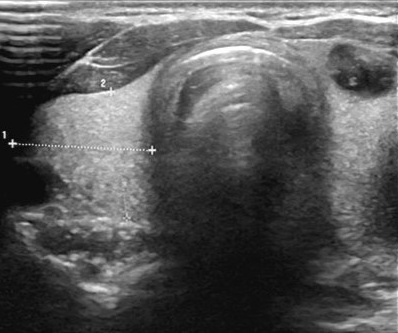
B-mode thyroid ultrasound.
The image carries calipers.
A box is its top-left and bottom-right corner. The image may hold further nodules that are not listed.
Benign nodule (needle biopsy): (323, 39), (398, 101).